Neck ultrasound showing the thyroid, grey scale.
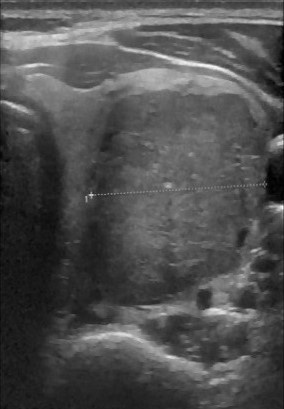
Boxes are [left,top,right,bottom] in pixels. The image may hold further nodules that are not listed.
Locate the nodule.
[77,82,268,306]
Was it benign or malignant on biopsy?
Malignant on needle biopsy.